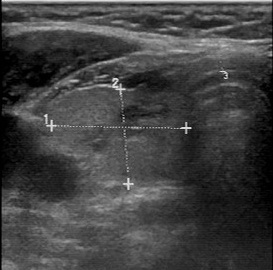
Still image from a thyroid ultrasound examination.
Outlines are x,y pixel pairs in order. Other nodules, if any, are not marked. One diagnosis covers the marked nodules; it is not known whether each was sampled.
Finding: There are two marked nodules (left to right): [83,128,79,139,82,145,89,149,102,149,107,146,111,141,113,130,107,126,94,126]; [165,110,161,104,146,103,121,110,120,115,125,120,157,115].
Diagnosis on record: benign, recorded for the image as a whole.